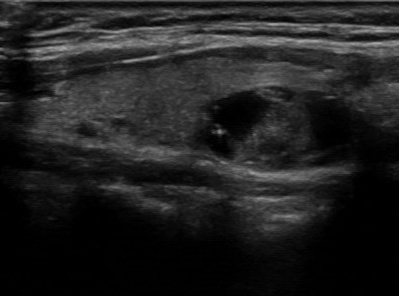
B-mode thyroid ultrasound.
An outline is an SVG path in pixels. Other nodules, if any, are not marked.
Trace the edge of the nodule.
M184 142L192 151L264 175L353 164L363 157L365 116L346 98L287 84H259L212 97L198 109L204 112Z
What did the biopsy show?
Needle biopsy: benign.